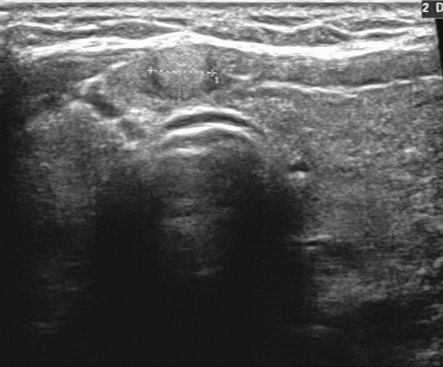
Thyroid sonogram, B-mode.
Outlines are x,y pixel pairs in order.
Biopsy-proven malignant nodule at [143,48,137,75,137,89,142,96,164,104,178,105,223,90,230,85,230,80,219,60,190,42,178,42,158,48].